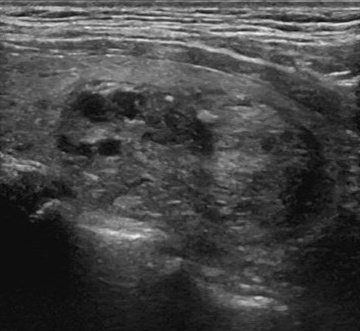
B-mode thyroid ultrasound.
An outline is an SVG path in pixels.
A thyroid nodule, benign on biopsy, at M62 98L56 132L60 164L72 195L93 211L144 223L188 243L242 249L283 246L329 218L336 181L322 140L281 105L206 83L152 85L96 76L78 81Z. Its width is about three quarters of the image's.